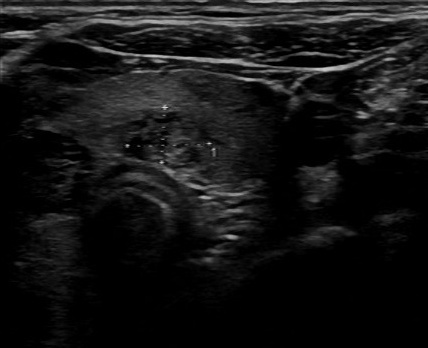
B-mode thyroid ultrasound.
Calipers have been placed.
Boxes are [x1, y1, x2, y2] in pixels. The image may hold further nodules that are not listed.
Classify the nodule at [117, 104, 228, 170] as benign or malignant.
Cytology from needle biopsy was benign.